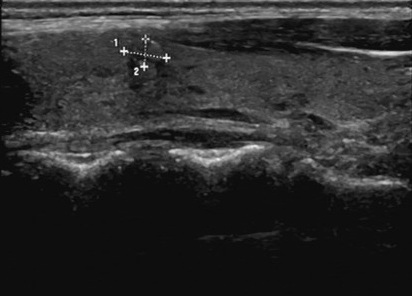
B-mode ultrasound of the thyroid.
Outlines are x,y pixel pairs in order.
Thyroid nodule: [121,49,120,59,128,68,145,71,153,71,163,67,167,62,169,54,163,45,150,39,136,39]. It is recorded as benign.